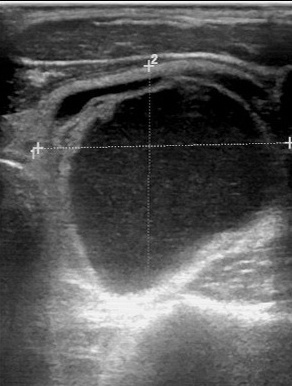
B-mode ultrasound of the thyroid.
The image carries calipers.
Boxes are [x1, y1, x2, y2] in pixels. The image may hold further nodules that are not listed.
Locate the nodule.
[46, 64, 284, 304]
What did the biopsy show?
Benign.